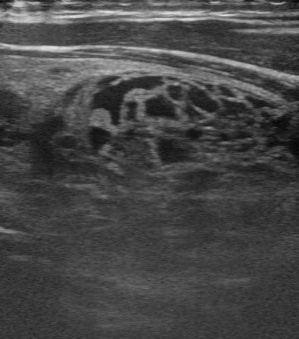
B-mode ultrasound of the thyroid.
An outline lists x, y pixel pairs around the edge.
Benign nodule (needle biopsy): [32, 134, 36, 175, 61, 185, 161, 194, 270, 194, 299, 181, 299, 128, 292, 113, 234, 84, 190, 73, 122, 68, 77, 79, 48, 103].